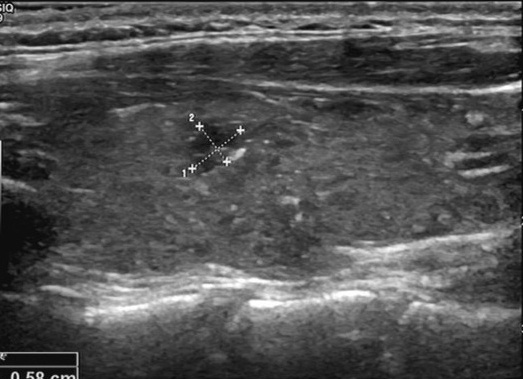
B-mode thyroid ultrasound.
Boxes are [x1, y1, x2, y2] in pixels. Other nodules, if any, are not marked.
{"nodules": [{"box": [188, 122, 246, 174]}], "biopsy": "malignant"}